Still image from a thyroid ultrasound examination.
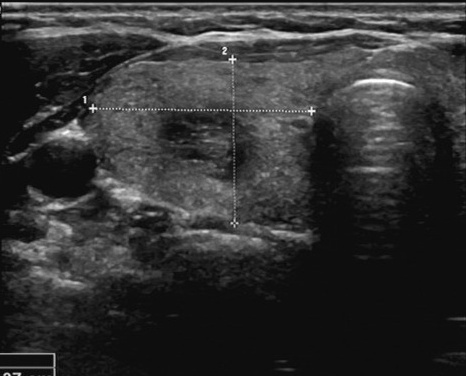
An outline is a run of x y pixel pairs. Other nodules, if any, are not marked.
A nodule is marked at 154 122 152 138 158 151 173 165 214 183 230 184 246 177 256 166 259 157 257 136 251 124 231 110 208 104 179 103 162 110.